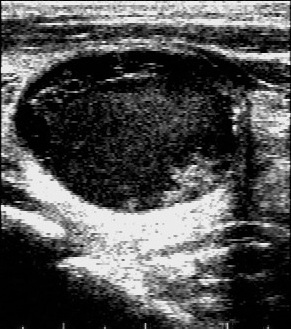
Thyroid sonogram, B-mode.
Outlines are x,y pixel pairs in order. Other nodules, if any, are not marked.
Thyroid nodule: [23,79,10,116,25,151,71,195,115,212,177,209,203,198,239,164,252,128,247,83,233,68,194,52,85,48,66,52]. Benign on needle biopsy.